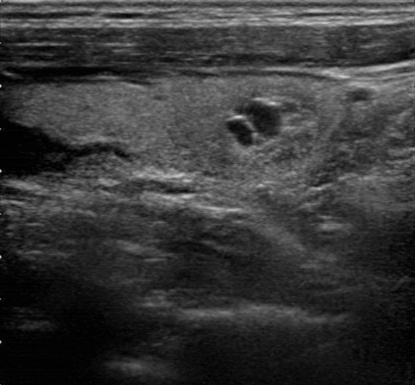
Still image from a thyroid ultrasound examination.
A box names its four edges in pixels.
A nodule is marked at left=225, top=93, right=325, bottom=178. It was benign on biopsy.